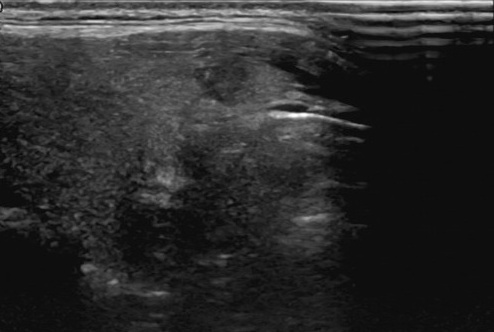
Thyroid sonogram, B-mode.
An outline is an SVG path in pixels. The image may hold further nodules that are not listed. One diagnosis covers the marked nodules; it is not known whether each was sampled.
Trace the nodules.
Two nodules are marked, from left to right: M231 123L172 133L145 143L122 159L108 222L129 285L159 288L198 279L250 245L257 216L256 163L248 142Z; M197 45L192 49L188 62L190 74L196 86L199 100L215 102L225 109L236 108L244 104L254 94L257 69L243 54L225 42L210 40Z.
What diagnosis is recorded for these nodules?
One diagnosis is recorded for this image: malignant.